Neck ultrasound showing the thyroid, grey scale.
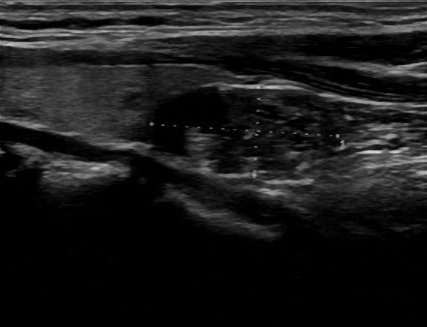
Calipers have been placed.
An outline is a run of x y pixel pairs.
Ultrasound: A focal thyroid nodule is seen at 122 133 126 144 164 159 244 176 344 177 360 165 360 148 348 113 326 99 288 89 183 92 129 121. It spans about three fifths of the image width.
Biopsy: benign.